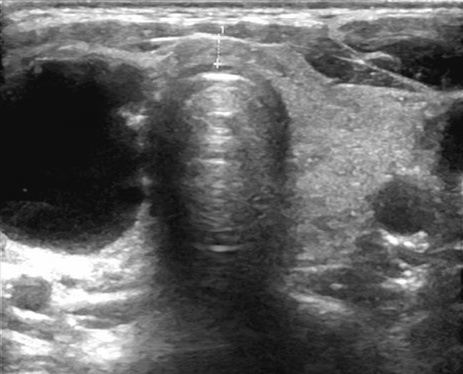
Grey-scale thyroid ultrasound image.
The image carries calipers.
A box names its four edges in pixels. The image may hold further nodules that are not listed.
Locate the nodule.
left=0, top=55, right=148, bottom=253
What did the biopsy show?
Benign on needle biopsy.